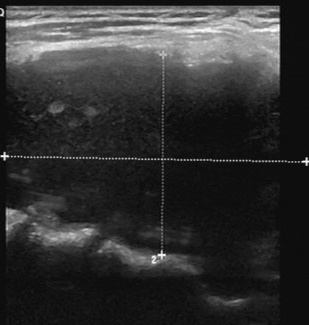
Still image from a thyroid ultrasound examination.
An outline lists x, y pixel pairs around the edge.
The nodule is at [11, 71, 4, 94, 4, 166, 24, 210, 118, 252, 154, 255, 234, 252, 255, 245, 270, 227, 280, 171, 275, 111, 231, 59, 99, 47, 48, 50]. Needle biopsy: benign.